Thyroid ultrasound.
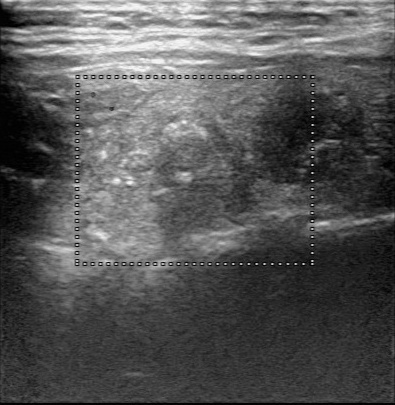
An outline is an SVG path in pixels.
Malignant nodule (needle biopsy): M143 120L139 150L141 186L156 218L174 227L214 233L239 229L250 220L258 203L260 164L255 154L226 130L220 120L193 107L162 110Z. It spans about a third of the image width.